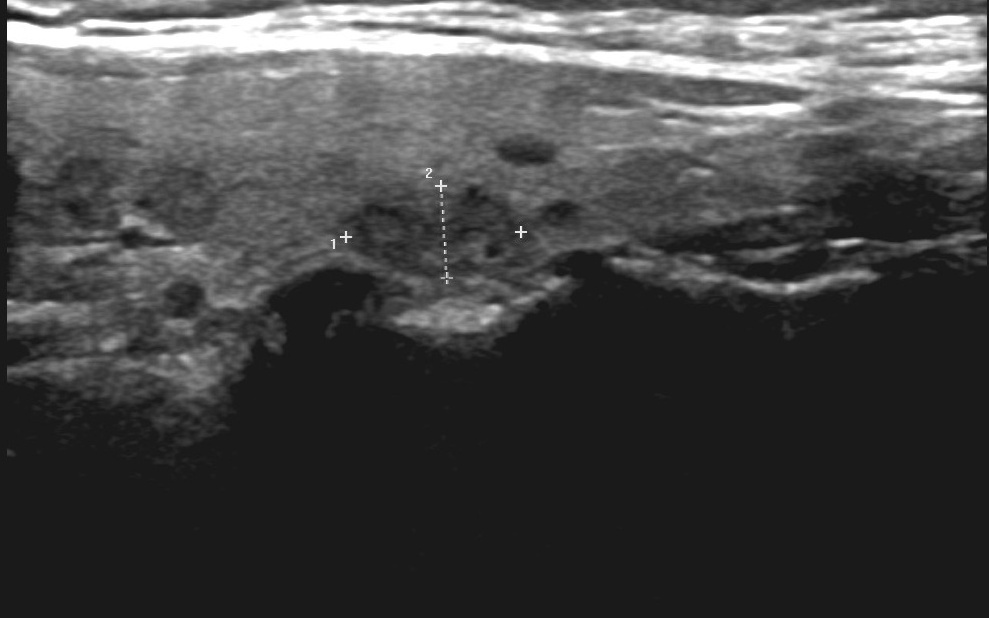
B-mode ultrasound of the thyroid.
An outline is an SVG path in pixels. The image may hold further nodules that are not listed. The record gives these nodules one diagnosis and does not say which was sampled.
There are two marked nodules (left to right): M32 199L35 220L56 239L170 244L195 238L211 225L219 196L214 177L175 148L137 133L80 131L44 161Z; M340 213L341 235L362 257L394 273L444 284L477 283L500 275L515 258L525 237L524 217L501 188L464 178L411 177L374 184L352 199Z. One diagnosis is recorded for this image: benign.